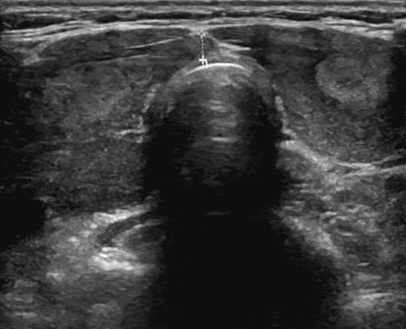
B-mode ultrasound of the thyroid.
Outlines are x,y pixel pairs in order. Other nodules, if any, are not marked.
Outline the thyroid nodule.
[406,30,389,39,267,22,140,26,0,49,14,89,0,111,9,135,0,193,64,223,144,206,159,89,224,56,274,83,286,127,322,160,406,155]
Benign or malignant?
Needle biopsy: benign.